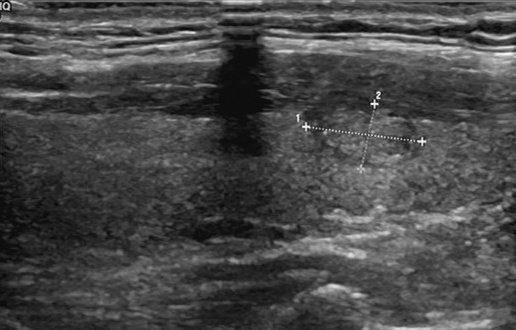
B-mode thyroid ultrasound.
Calipers have been placed.
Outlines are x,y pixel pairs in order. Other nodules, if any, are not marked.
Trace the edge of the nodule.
[308,113,308,121,313,135,330,153,346,160,400,164,411,158,417,147,417,138,405,116,393,106,370,98,335,96,319,101]
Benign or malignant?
Benign.